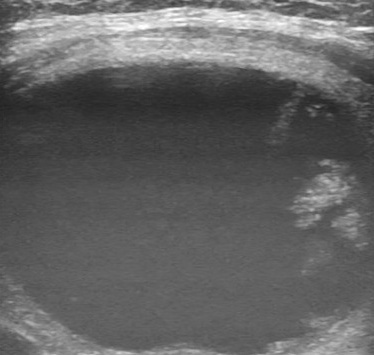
B-mode ultrasound of the thyroid.
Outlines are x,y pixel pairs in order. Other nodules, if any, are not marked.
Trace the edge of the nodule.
[0,88,0,272,81,339,122,351,262,354,317,342,368,314,374,125,343,97,207,59,107,62]
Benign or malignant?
Biopsy result: benign.